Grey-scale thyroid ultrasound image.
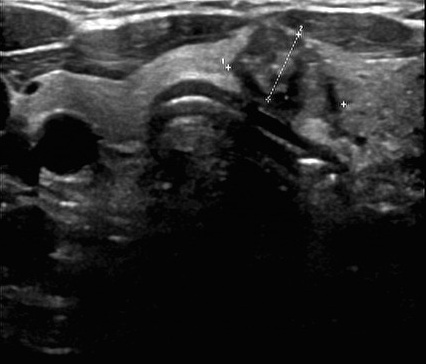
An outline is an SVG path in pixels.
nodule: M232 53L226 67L247 95L261 107L272 112L297 116H344L347 109L345 86L329 53L312 37L292 29H261L248 35Z
biopsy: malignant